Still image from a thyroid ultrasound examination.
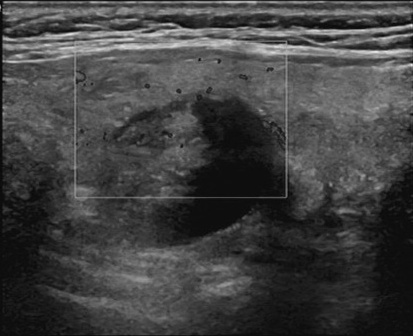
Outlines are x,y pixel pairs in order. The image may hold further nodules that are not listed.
Finding: Thyroid nodule: [267,105,234,79,183,67,142,68,97,88,69,110,55,148,52,192,64,227,92,246,179,247,252,222,277,198,281,182,278,124].
Biopsy outcome: benign.